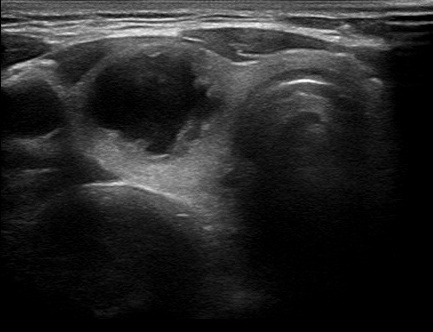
Thyroid sonogram, B-mode.
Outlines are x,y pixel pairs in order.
The nodule is at [99,63,85,86,85,116,104,139,139,157,179,159,198,148,211,135,226,110,227,89,221,72,210,60,189,50,167,47,126,50]. Benign on needle biopsy.